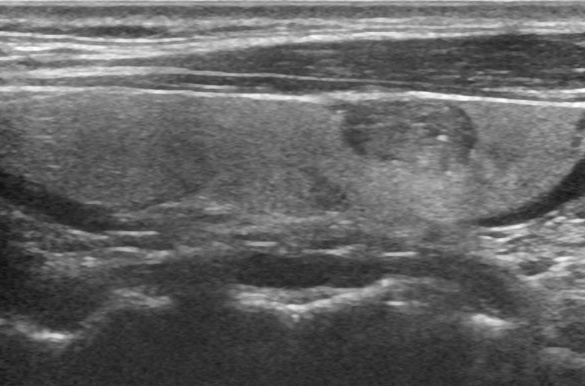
Still image from a thyroid ultrasound examination.
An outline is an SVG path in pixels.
Location: M321 106L331 117L343 147L352 155L426 178H457L482 149L484 131L464 99L327 98Z
Cytology: malignant